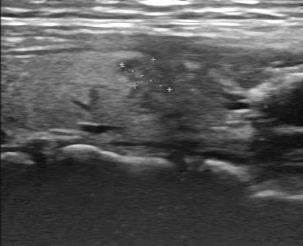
B-mode ultrasound of the thyroid.
Calipers are visible.
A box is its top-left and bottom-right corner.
Ultrasound: There is a thyroid nodule at (114, 57), (176, 94).
Biopsy: benign.